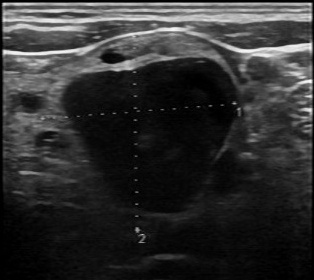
B-mode ultrasound of the thyroid.
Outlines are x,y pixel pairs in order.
Thyroid nodule: [186,31,128,35,97,45,52,76,44,99,44,143,59,184,72,202,126,229,165,225,203,199,244,114,245,92,228,56]. Biopsy result: benign.